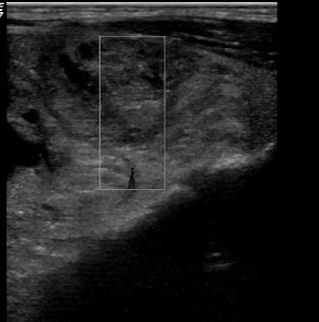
Still image from a thyroid ultrasound examination.
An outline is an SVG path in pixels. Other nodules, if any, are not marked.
A nodule is marked at M49 42L41 59L40 89L48 113L63 128L90 138L137 141L153 138L169 123L175 67L161 34L145 26L89 25L63 30Z. Its width is about two fifths of the image's. It was benign on biopsy.